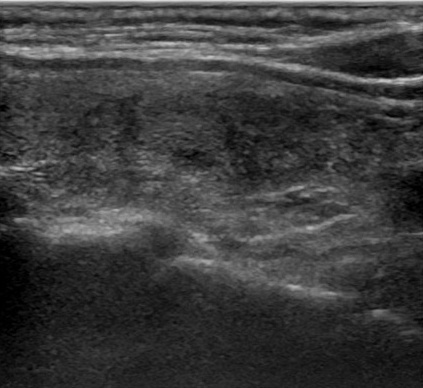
Still image from a thyroid ultrasound examination.
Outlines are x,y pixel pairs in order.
Benign nodule (needle biopsy): [26,155,48,208,148,213,235,260,376,246,406,230,423,205,423,123,401,101,348,102,264,86,136,87,49,117].